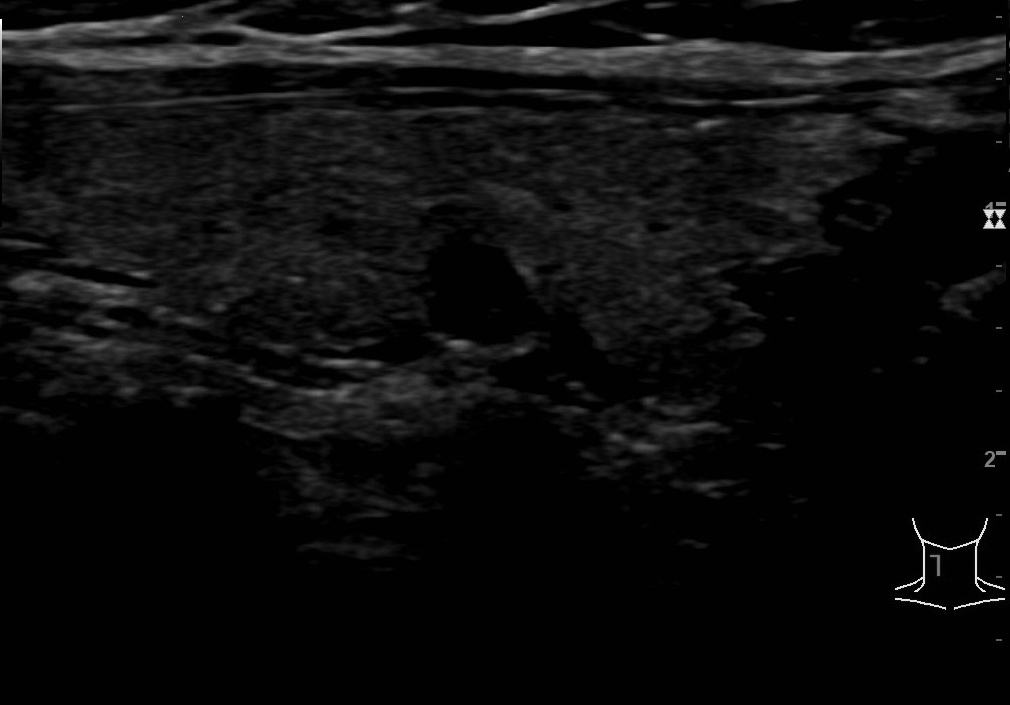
Thyroid sonogram, B-mode.
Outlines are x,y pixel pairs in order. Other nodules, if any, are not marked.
A thyroid nodule, malignant on biopsy, at [445,202,421,220,417,243,428,317,446,335,468,349,513,351,527,345,539,333,507,233,466,206].